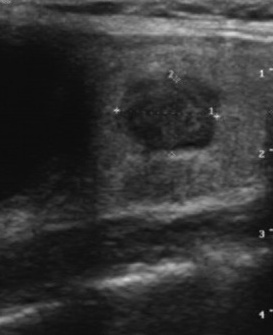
Thyroid sonogram, B-mode.
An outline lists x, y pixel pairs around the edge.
Nodule: [122, 85, 113, 108, 110, 128, 118, 133, 130, 151, 142, 160, 153, 156, 196, 151, 211, 144, 225, 94, 220, 89, 182, 72, 136, 74]
Biopsy result: malignant